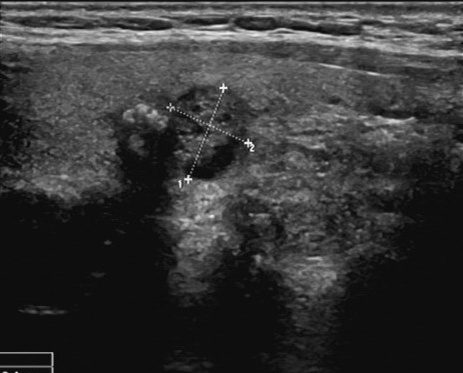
B-mode thyroid ultrasound.
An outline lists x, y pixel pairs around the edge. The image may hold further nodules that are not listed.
{"nodules": [{"outline": [110, 109, 111, 131, 125, 150, 186, 182, 226, 180, 237, 173, 252, 154, 253, 135, 244, 106, 236, 94, 222, 86, 190, 85, 169, 104, 128, 100]}], "biopsy": "malignant"}